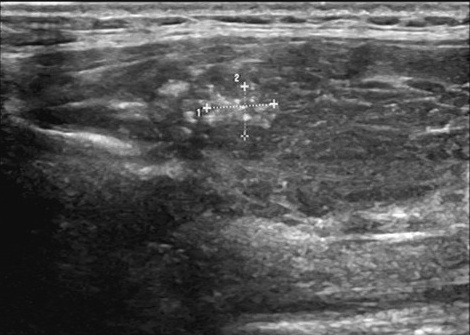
Thyroid sonogram, B-mode.
Calipers are visible.
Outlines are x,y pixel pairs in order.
Finding: The nodule is at [153,85,148,121,151,136,160,146,231,151,246,149,270,136,278,106,277,93,234,66,200,63,180,65,163,73].
Biopsy outcome: malignant.